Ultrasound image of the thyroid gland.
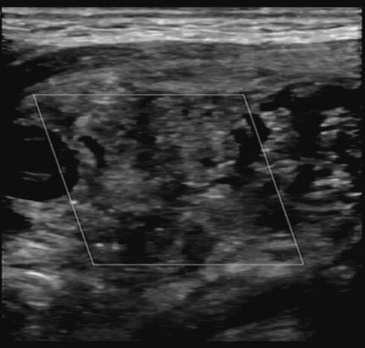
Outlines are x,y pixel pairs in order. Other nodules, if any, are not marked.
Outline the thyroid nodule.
[362,78,131,92,92,109,81,143,81,187,94,241,135,270,178,280,234,270,364,271]
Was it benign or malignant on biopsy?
Needle biopsy: benign.